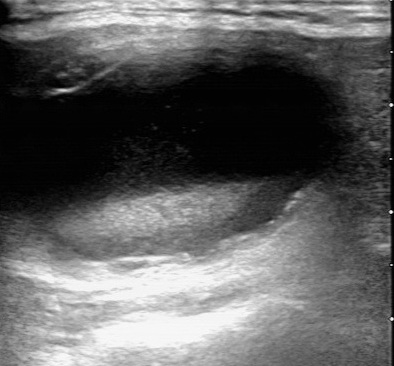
B-mode thyroid ultrasound.
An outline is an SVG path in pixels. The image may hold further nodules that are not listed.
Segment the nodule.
M0 101V200L19 224L73 258L244 242L306 182L353 173L359 150L337 83L301 51L274 45H134L70 56L15 74Z
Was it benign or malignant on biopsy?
Benign.